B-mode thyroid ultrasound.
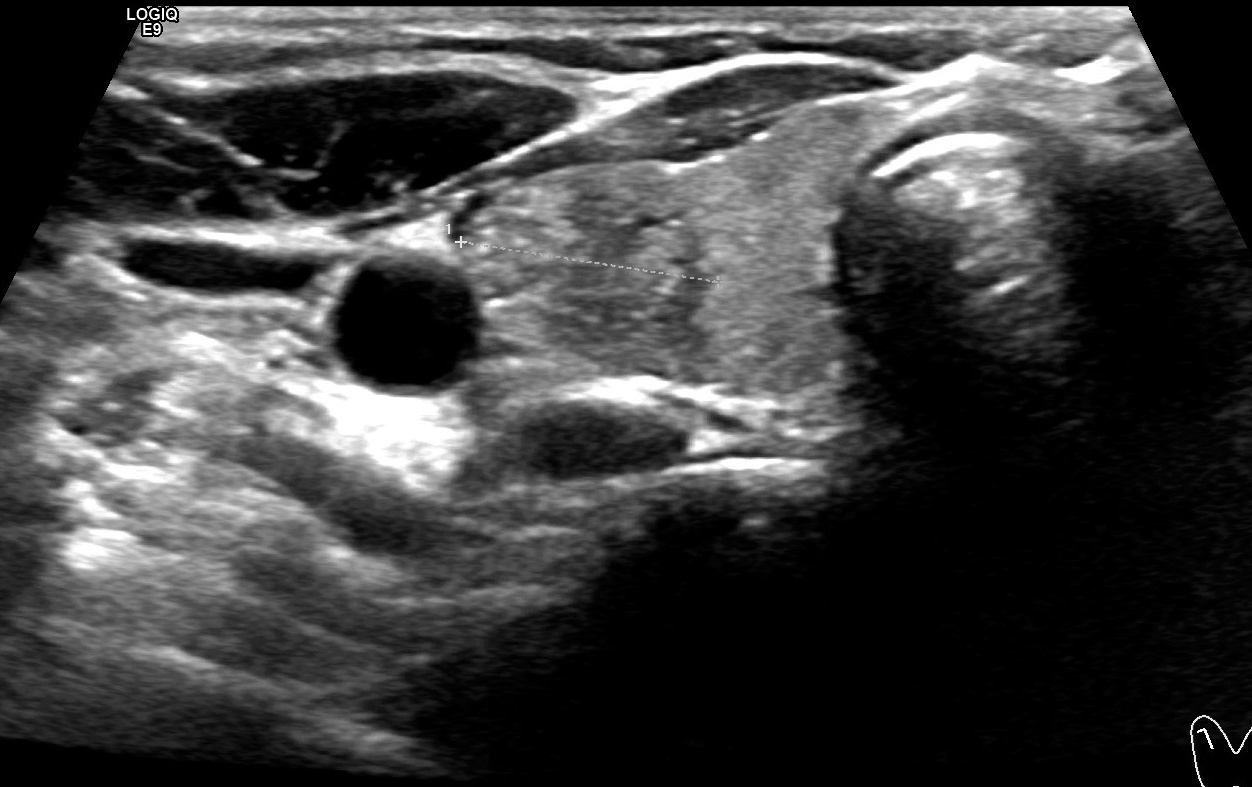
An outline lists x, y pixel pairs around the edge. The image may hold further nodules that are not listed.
{"nodules": [{"outline": [442, 218, 488, 332, 520, 350, 608, 375, 722, 387, 731, 365, 713, 333, 693, 317, 722, 290, 722, 259, 663, 160, 571, 164, 500, 189, 479, 187]}], "biopsy": "benign"}